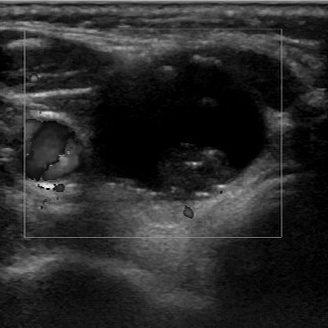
Thyroid ultrasound.
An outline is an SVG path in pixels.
The nodule is at M292 64L267 51L206 42L158 48L118 64L101 77L83 113L86 152L96 177L156 209L179 210L218 199L267 162L274 131L302 88Z. It was benign on biopsy.